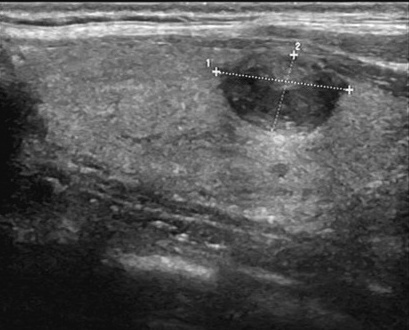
Thyroid sonogram, B-mode.
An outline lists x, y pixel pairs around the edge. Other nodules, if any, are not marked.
{"nodules": [{"outline": [230, 65, 226, 77, 226, 93, 232, 105, 242, 115, 267, 127, 284, 131, 313, 130, 331, 122, 339, 110, 346, 89, 345, 79, 329, 63, 285, 46, 261, 46, 246, 50]}], "biopsy": "benign"}